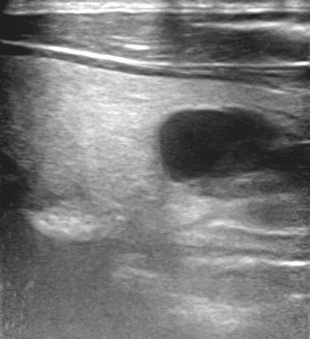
Neck ultrasound showing the thyroid, grey scale.
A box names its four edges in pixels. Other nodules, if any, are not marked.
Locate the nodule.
left=160, top=104, right=309, bottom=199
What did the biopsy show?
Benign.